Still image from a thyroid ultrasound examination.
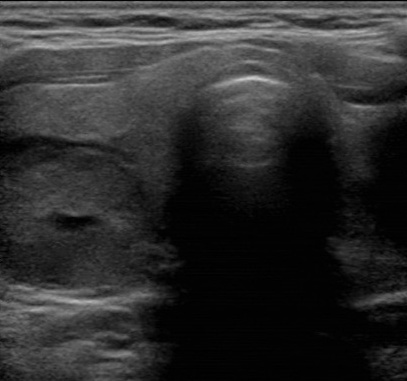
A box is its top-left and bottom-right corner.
Nodule: (0, 131), (182, 299)
Biopsy result: benign